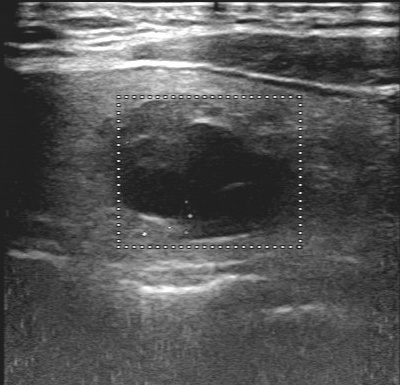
Ultrasound image of the thyroid gland.
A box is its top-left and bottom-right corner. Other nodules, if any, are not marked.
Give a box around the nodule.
(103, 94), (297, 239)
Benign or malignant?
Benign.